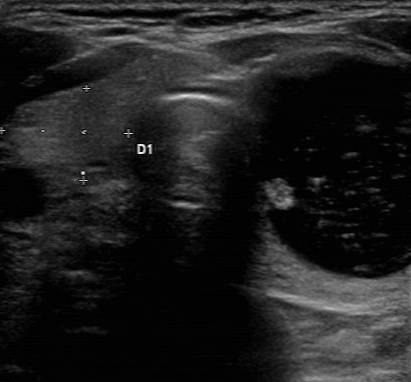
B-mode thyroid ultrasound.
Calipers are visible.
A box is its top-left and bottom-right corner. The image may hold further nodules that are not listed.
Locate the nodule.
(241, 46), (411, 281)
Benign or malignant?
Needle biopsy: benign.